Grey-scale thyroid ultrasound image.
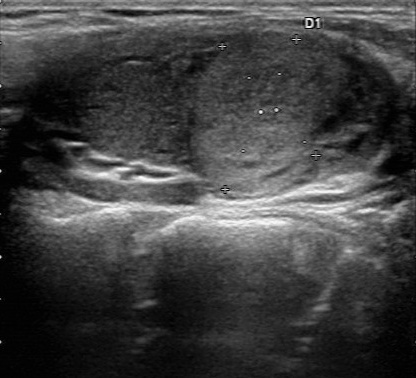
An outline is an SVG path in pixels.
A focal thyroid nodule is seen at M331 37L313 30H249L224 43L216 58L198 73L183 124L187 163L214 198L257 200L319 178L316 134L337 117L354 69Z. Benign on needle biopsy.